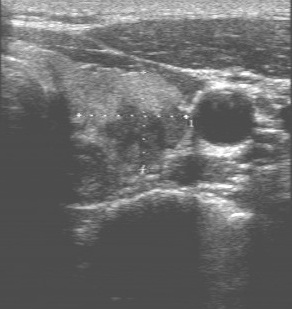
Thyroid sonogram, B-mode.
Calipers are visible.
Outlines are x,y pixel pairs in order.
Finding: Thyroid nodule: [171,97,158,92,162,106,154,110,140,99,129,94,124,95,114,114,102,120,96,130,95,136,126,174,159,177,168,152,191,130,195,118].
Biopsy outcome: malignant.